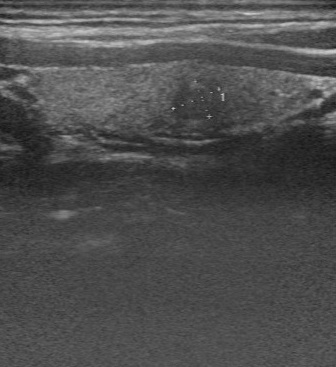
B-mode ultrasound of the thyroid.
The image carries calipers.
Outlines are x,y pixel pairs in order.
Finding: There is a thyroid nodule at [179,79,175,88,174,95,168,106,172,116,181,121,207,123,221,115,226,106,228,94,224,86,220,82,195,76,184,76]. Its width is about a sixth of the image's.
Biopsy outcome: malignant.